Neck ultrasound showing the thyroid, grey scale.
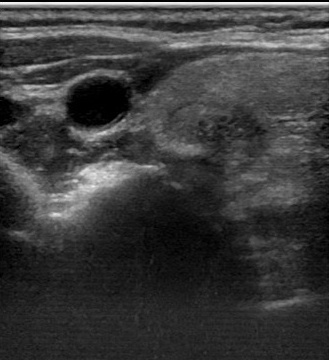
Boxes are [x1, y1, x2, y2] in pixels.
nodule: [191, 105, 267, 172]
biopsy: malignant